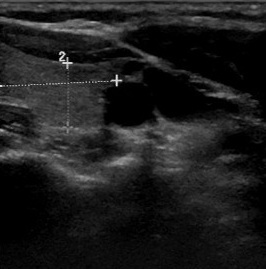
Still image from a thyroid ultrasound examination.
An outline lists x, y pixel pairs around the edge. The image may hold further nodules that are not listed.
{"nodules": [{"outline": [0, 79, 0, 92, 5, 98, 25, 107, 38, 119, 44, 130, 55, 132, 81, 132, 98, 122, 104, 113, 105, 92, 117, 84, 116, 80, 105, 72, 55, 61, 13, 69]}], "biopsy": "benign"}